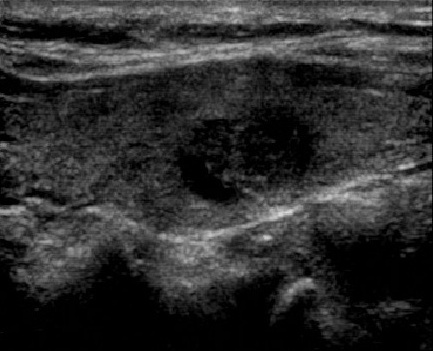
B-mode ultrasound of the thyroid.
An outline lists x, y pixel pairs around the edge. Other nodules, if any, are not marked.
{"nodules": [{"outline": [318, 124, 299, 114, 287, 100, 261, 102, 241, 114, 221, 119, 198, 117, 183, 129, 173, 153, 179, 181, 194, 197, 215, 209, 254, 201, 309, 177, 318, 159]}], "biopsy": "malignant"}